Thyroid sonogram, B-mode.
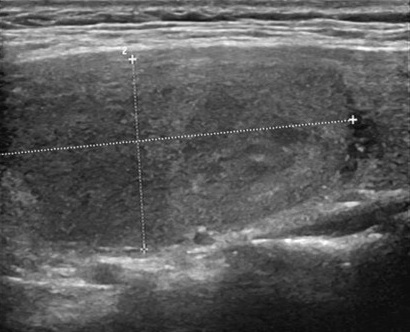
The image carries calipers.
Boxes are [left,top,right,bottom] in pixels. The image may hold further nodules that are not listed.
A nodule is marked at [1,47,354,251]. It was benign on biopsy.